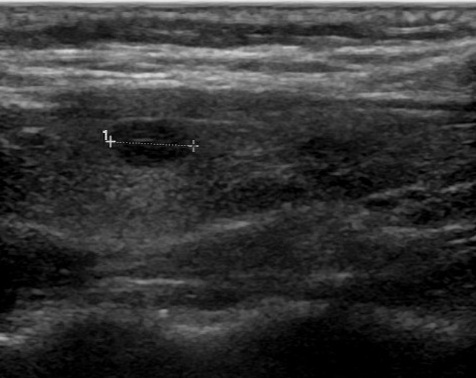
B-mode ultrasound of the thyroid.
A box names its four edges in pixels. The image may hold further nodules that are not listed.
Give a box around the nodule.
left=108, top=116, right=195, bottom=170
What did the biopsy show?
It was benign on biopsy.